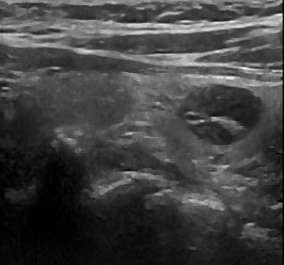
Neck ultrasound showing the thyroid, grey scale.
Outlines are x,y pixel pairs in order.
A thyroid nodule, benign on biopsy, at [193,83,178,102,173,112,175,118,185,124,202,145,228,147,238,144,252,134,262,122,265,105,261,97,252,89,214,81].